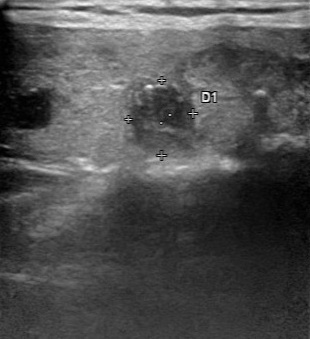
B-mode thyroid ultrasound.
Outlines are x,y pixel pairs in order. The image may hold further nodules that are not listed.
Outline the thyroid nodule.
[131,76,123,92,125,139,132,146,159,158,178,159,196,151,209,138,208,133,195,121,197,87,192,80,178,71,144,71]
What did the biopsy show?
It was malignant on biopsy.